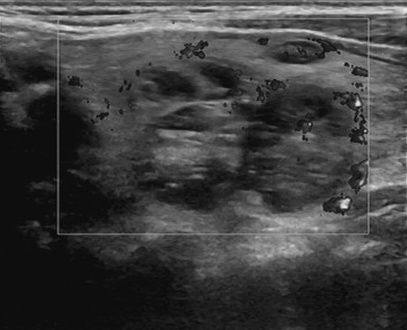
Still image from a thyroid ultrasound examination.
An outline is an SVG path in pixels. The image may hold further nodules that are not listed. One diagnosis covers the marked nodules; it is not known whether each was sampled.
Location 1: M108 114L111 164L129 198L173 212L319 207L338 195L361 121L350 86L214 59L133 60Z
Location 2: M263 45L264 52L280 62L320 63L326 53L319 43L309 38L290 34L288 39L284 42Z
Diagnosis: benign (for the image as a whole)